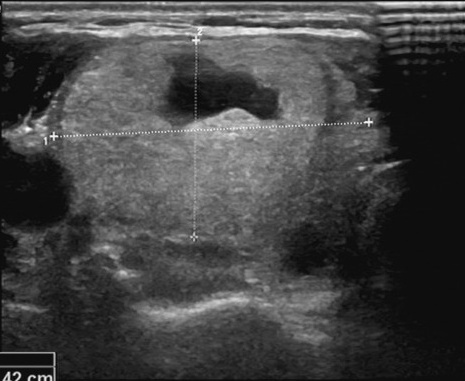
Neck ultrasound showing the thyroid, grey scale.
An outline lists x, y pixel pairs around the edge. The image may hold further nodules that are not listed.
{"nodules": [{"outline": [336, 93, 322, 54, 306, 45, 127, 45, 101, 55, 68, 81, 58, 101, 58, 137, 70, 153, 97, 158, 224, 161, 291, 156, 316, 149, 332, 135]}], "biopsy": "benign"}